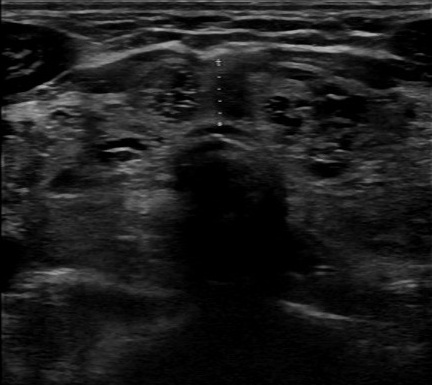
Neck ultrasound showing the thyroid, grey scale.
Calipers have been placed.
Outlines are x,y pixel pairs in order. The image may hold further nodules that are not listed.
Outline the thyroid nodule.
[432,103,283,65,200,73,170,65,127,86,48,93,7,108,5,183,72,195,167,185,180,131,236,116,316,183,345,197,373,196,432,177]
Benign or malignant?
Cytology from needle biopsy was benign.